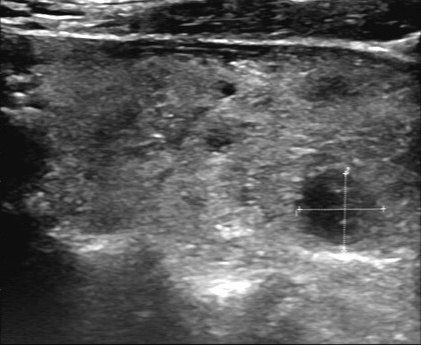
Neck ultrasound showing the thyroid, grey scale.
The image carries calipers.
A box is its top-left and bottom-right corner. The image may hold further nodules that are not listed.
Location: (294, 171), (381, 247)
Cytology: benign